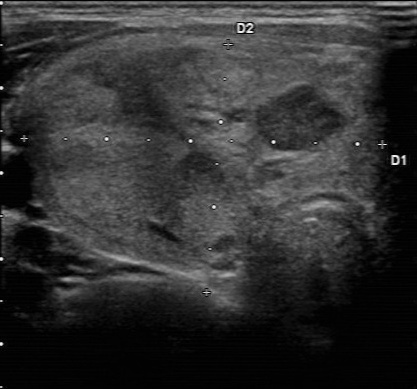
Still image from a thyroid ultrasound examination.
Calipers have been placed.
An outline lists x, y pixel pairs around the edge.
Ultrasound: There is a thyroid nodule at [62, 63, 30, 121, 44, 205, 143, 259, 195, 270, 228, 266, 278, 167, 335, 137, 351, 118, 328, 92, 217, 45, 161, 41].
Biopsy: benign.